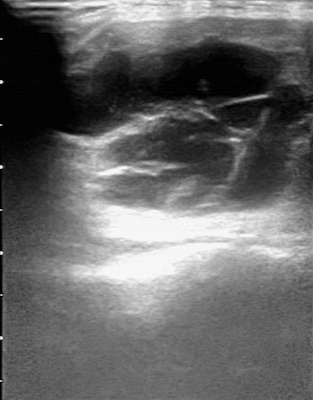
B-mode thyroid ultrasound.
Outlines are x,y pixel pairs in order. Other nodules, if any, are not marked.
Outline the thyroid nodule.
[313,70,290,52,233,33,91,51,50,76,48,145,82,193,104,206,186,219,283,213,313,196]
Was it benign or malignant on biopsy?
Benign.